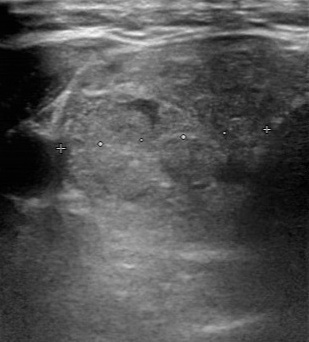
Thyroid sonogram, B-mode.
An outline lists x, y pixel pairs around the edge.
Finding: The nodule is at [309, 42, 223, 32, 120, 47, 87, 59, 72, 79, 56, 130, 68, 181, 98, 214, 144, 235, 236, 243, 306, 232].
Biopsy outcome: benign.